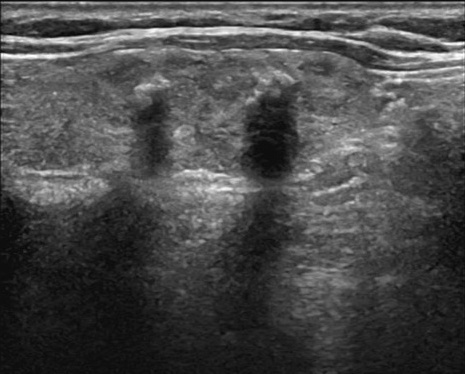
B-mode thyroid ultrasound.
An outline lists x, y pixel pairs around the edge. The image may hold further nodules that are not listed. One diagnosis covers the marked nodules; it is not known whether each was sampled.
nodule 1: [139, 70, 127, 82, 128, 103, 141, 111, 161, 110, 170, 102, 174, 90, 169, 77, 162, 70]
nodule 2: [267, 62, 256, 73, 249, 87, 245, 103, 246, 107, 252, 116, 284, 117, 296, 115, 299, 97, 296, 75, 282, 63]
diagnosis: benign (for the image as a whole)